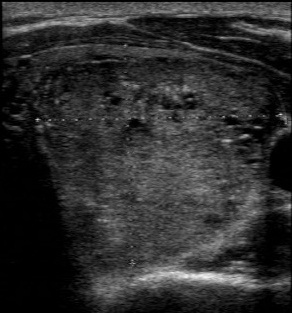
Neck ultrasound showing the thyroid, grey scale.
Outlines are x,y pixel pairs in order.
Findings: The nodule is at [48,58,29,81,32,145,45,167,69,254,87,283,175,270,247,214,270,145,287,127,276,77,209,50,157,57,90,45].
Cytology: malignant.